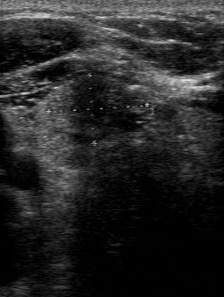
B-mode ultrasound of the thyroid.
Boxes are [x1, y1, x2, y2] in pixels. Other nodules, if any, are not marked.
{"nodules": [{"box": [47, 71, 184, 149]}], "biopsy": "benign"}